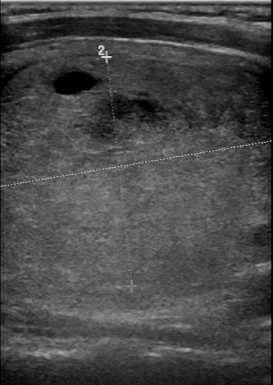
Still image from a thyroid ultrasound examination.
Calipers are visible.
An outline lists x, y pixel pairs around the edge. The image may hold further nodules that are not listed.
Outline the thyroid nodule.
[30, 54, 2, 70, 0, 207, 39, 266, 84, 293, 138, 294, 216, 261, 273, 173, 271, 74, 178, 52]
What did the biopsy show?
Benign.